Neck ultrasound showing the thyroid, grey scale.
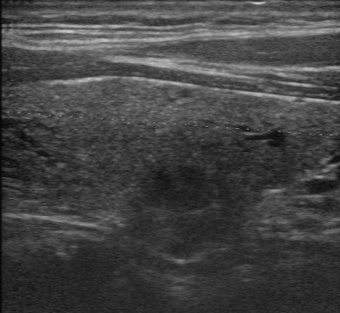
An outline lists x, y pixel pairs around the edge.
nodule: [143, 187, 144, 199, 150, 207, 173, 213, 200, 209, 208, 205, 218, 196, 217, 185, 206, 174, 199, 170, 187, 168, 163, 168, 151, 174]
biopsy: benign